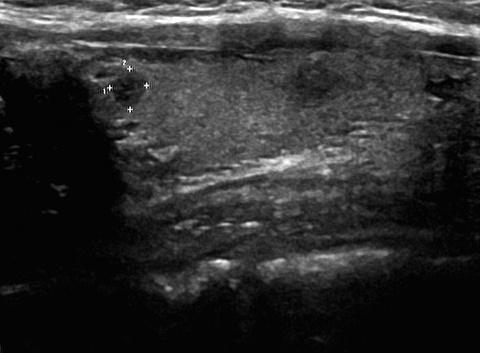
Still image from a thyroid ultrasound examination.
Calipers are visible.
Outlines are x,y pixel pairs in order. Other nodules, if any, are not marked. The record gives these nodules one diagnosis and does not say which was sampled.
Ultrasound: Two nodules are marked, from left to right: [129,67,115,70,109,75,106,80,107,97,111,105,121,112,138,108,143,102,147,91,145,78,135,69]; [322,62,307,62,300,65,293,72,287,86,287,91,291,97,296,100,313,102,329,95,335,86,335,74,332,68].
Diagnosis: malignant, recorded for the image as a whole.